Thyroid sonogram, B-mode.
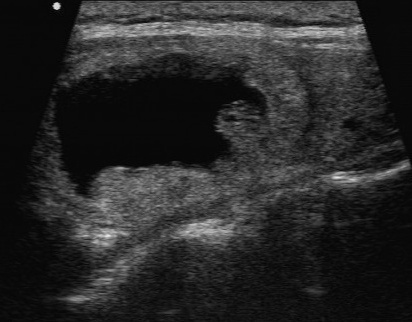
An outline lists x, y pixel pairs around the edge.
A thyroid nodule, benign on biopsy, at [296, 65, 248, 42, 143, 40, 77, 51, 63, 62, 36, 131, 36, 203, 44, 225, 76, 249, 105, 251, 254, 189, 313, 125, 316, 95]. It spans about two thirds of the image width.